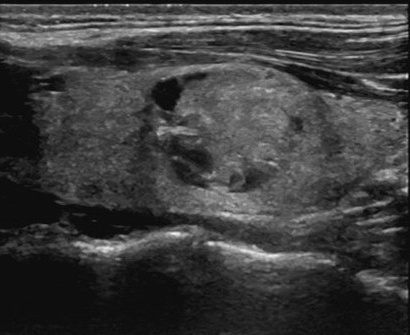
Grey-scale thyroid ultrasound image.
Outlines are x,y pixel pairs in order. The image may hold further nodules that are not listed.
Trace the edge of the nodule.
[120,143,134,149,130,170,163,169,166,179,180,187,236,196,264,191,310,165,325,167,341,151,334,114,305,82,271,70,230,66,156,77,135,110,139,126]
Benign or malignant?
Benign on needle biopsy.